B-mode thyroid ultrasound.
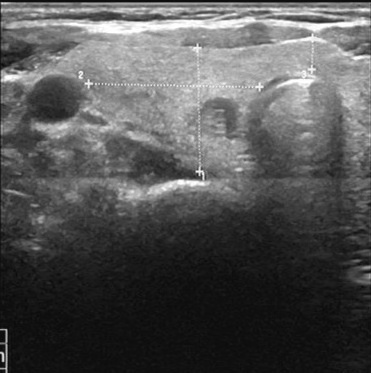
Calipers have been placed.
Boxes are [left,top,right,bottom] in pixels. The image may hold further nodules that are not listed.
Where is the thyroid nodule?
[190,95,240,140]
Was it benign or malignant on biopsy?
Benign.